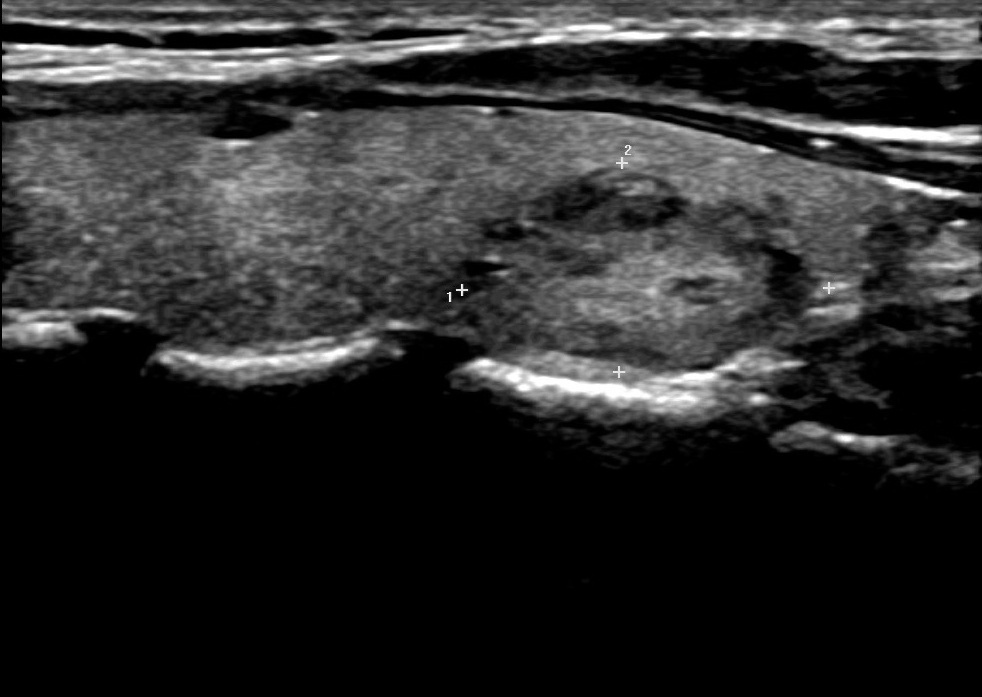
Neck ultrasound showing the thyroid, grey scale.
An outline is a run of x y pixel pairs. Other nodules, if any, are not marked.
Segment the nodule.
428 320 640 373 718 369 793 330 817 298 820 268 780 189 732 194 672 178 667 166 590 164 482 202 466 218 458 253 426 282
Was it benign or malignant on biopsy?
Benign.